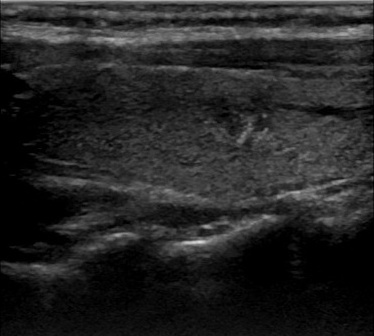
Grey-scale thyroid ultrasound image.
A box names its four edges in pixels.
Finding: A focal thyroid nodule is seen at left=193, top=81, right=275, bottom=157. Its width is about a fifth of the image's.
Biopsy outcome: malignant.